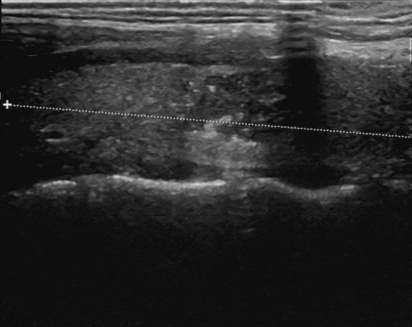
Neck ultrasound showing the thyroid, grey scale.
Calipers are visible.
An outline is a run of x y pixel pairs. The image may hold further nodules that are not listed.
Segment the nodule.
292 77 287 67 206 72 200 81 188 77 177 95 161 106 154 132 166 145 183 155 186 136 196 134 223 137 259 149 262 135 286 132 293 107
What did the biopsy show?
Biopsy result: malignant.